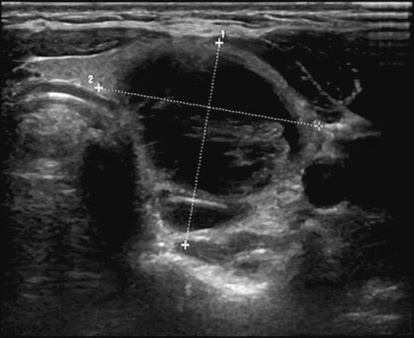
Thyroid sonogram, B-mode.
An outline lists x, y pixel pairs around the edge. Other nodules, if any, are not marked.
{"nodules": [{"outline": [179, 40, 126, 58, 112, 77, 112, 87, 126, 112, 150, 204, 162, 225, 189, 237, 215, 238, 256, 225, 284, 202, 295, 185, 306, 136, 289, 93, 262, 65, 224, 41]}], "biopsy": "benign"}